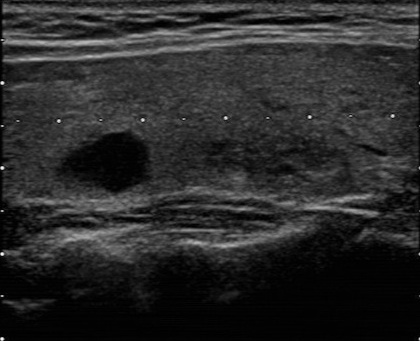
Still image from a thyroid ultrasound examination.
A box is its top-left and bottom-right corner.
There is a thyroid nodule at (56, 129), (154, 197). Cytology from needle biopsy was malignant.